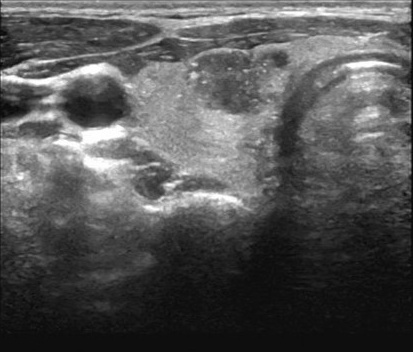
Neck ultrasound showing the thyroid, grey scale.
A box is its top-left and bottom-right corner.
Biopsy-proven malignant nodule at (182, 47), (292, 118). Its width is about a quarter of the image's.